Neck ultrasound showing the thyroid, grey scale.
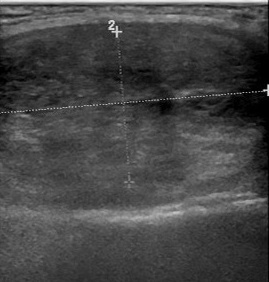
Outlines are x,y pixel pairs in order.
Finding: The nodule is at [268,49,257,38,204,29,133,29,0,45,0,165,84,187,171,187,249,170,269,151].
Biopsy outcome: benign.